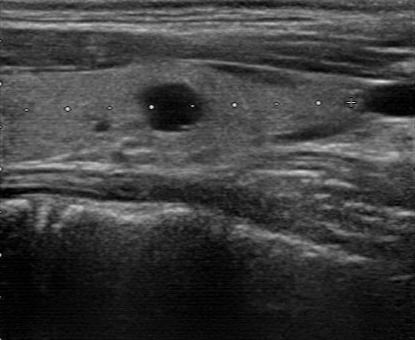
Neck ultrasound showing the thyroid, grey scale.
Calipers have been placed.
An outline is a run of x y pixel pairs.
A nodule is marked at 147 89 143 96 142 108 144 116 152 128 163 131 180 131 198 127 205 117 207 109 204 99 197 90 187 83 176 81 162 82. Benign on needle biopsy.